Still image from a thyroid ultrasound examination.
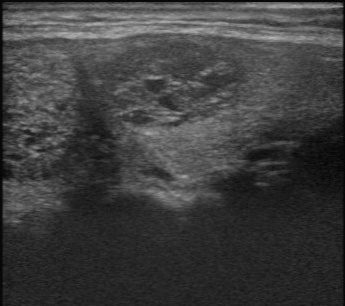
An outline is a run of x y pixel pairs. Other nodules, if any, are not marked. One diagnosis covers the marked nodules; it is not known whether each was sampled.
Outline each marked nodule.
Two nodules are marked, from left to right: 54 51 25 54 3 67 2 178 12 184 41 175 70 148 77 119 78 74 63 55; 237 62 227 53 187 41 143 44 110 59 104 77 110 101 120 115 142 125 187 125 220 116 234 104 240 89.
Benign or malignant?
One diagnosis is recorded for this image: benign.